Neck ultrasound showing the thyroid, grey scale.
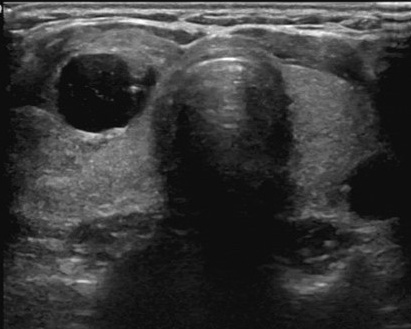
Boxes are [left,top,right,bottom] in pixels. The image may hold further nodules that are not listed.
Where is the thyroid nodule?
[55,51,159,135]
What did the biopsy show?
Benign.